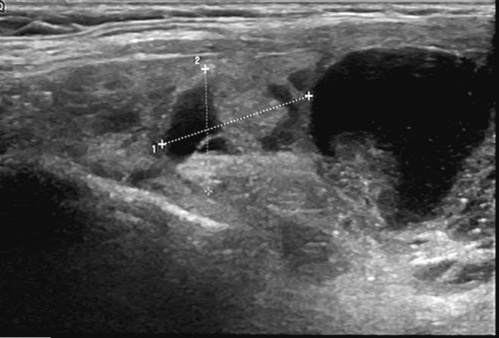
B-mode thyroid ultrasound.
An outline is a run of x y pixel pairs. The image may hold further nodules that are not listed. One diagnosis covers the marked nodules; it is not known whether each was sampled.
There are two marked nodules (left to right): 197 66 175 76 158 96 151 116 153 144 163 163 186 184 206 192 238 191 273 170 294 137 297 103 278 83 257 72 229 66; 327 60 311 72 311 138 319 173 358 221 424 221 453 188 486 136 490 119 486 75 478 64 459 54 412 45 369 45. The diagnosis recorded for this image is benign.